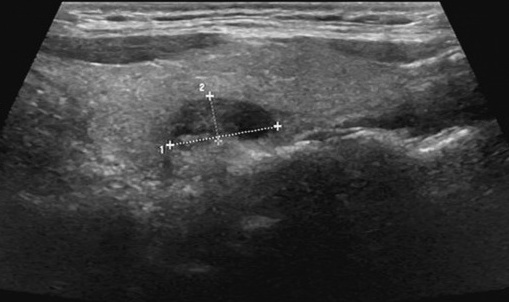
Neck ultrasound showing the thyroid, grey scale.
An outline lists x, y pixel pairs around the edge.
Ultrasound: A nodule is marked at [162, 127, 163, 140, 169, 149, 189, 152, 253, 148, 274, 137, 279, 128, 273, 113, 256, 100, 243, 94, 208, 94, 194, 97, 169, 110, 163, 119].
Biopsy: malignant.